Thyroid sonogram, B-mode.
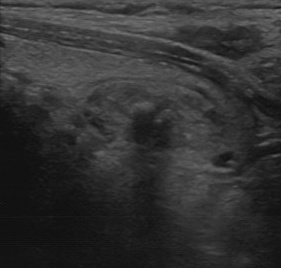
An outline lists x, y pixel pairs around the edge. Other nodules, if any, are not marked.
The nodule is at [75, 110, 90, 147, 122, 167, 167, 167, 214, 176, 238, 170, 234, 132, 223, 102, 202, 84, 176, 78, 122, 76, 92, 84]. Needle biopsy: benign.